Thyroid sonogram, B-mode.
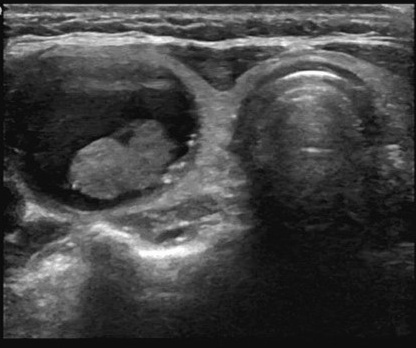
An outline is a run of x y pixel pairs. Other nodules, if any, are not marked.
Ultrasound: A nodule is marked at 165 66 115 54 47 56 28 65 6 96 4 179 15 182 33 203 80 223 147 206 171 192 194 170 205 132 200 98.
Biopsy: benign.